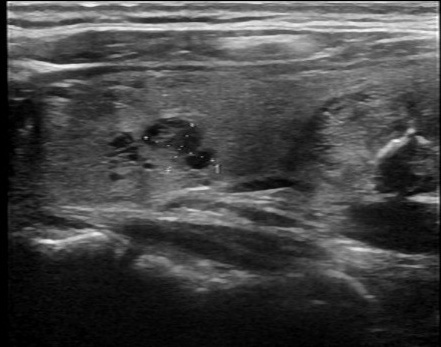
Grey-scale thyroid ultrasound image.
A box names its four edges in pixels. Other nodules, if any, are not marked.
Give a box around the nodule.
left=104, top=113, right=220, bottom=196
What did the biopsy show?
Cytology from needle biopsy was benign.